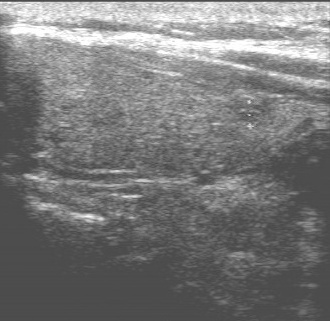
B-mode thyroid ultrasound.
The image carries calipers.
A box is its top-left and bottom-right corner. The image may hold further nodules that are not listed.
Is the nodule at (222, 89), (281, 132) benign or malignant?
Malignant.